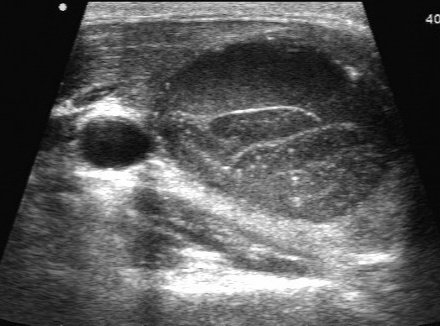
Grey-scale thyroid ultrasound image.
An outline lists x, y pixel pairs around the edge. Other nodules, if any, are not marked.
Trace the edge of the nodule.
[153, 87, 143, 129, 161, 163, 201, 192, 257, 220, 314, 231, 341, 224, 388, 200, 407, 169, 412, 134, 390, 74, 377, 62, 329, 41, 274, 32, 209, 41, 178, 54]
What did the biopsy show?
It was benign on biopsy.